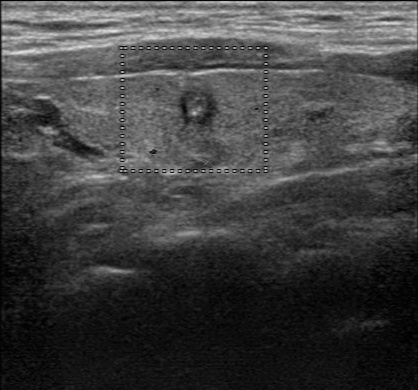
Ultrasound image of the thyroid gland.
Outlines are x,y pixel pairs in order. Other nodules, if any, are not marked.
Finding: A focal thyroid nodule is seen at [184,88,178,98,178,105,182,115,182,122,198,124,209,129,220,116,217,97,208,88].
Diagnosis on record: malignant.